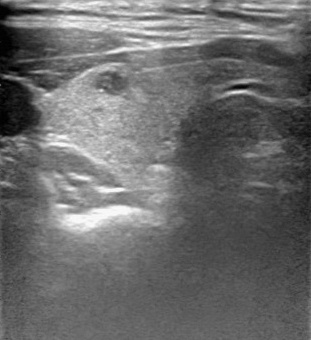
Thyroid sonogram, B-mode.
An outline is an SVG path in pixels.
There is a thyroid nodule at M97 78V89L104 94L119 96L127 92L129 89V74L122 71L104 70L99 74Z. It is recorded as benign.